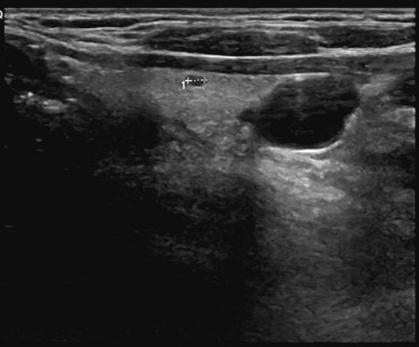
Still image from a thyroid ultrasound examination.
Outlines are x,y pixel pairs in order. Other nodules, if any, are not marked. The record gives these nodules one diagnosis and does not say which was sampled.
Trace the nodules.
There are two marked nodules (left to right): [185,73,184,87,191,89,205,88,207,75]; [355,91,348,81,343,79,312,77,280,80,265,87,243,109,242,117,252,135,268,147,286,150,325,147,343,136,356,108].
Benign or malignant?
The diagnosis recorded for this image is benign.